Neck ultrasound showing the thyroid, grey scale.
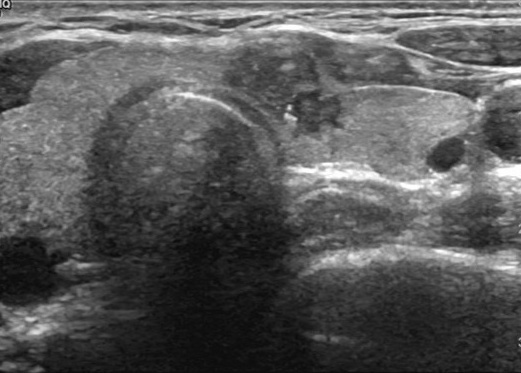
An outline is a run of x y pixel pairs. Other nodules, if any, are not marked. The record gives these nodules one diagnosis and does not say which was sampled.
There are two marked nodules (left to right): 234 60 230 68 232 82 259 109 288 129 309 137 323 137 333 134 344 125 345 114 342 107 330 94 316 67 305 56 282 50 266 50 243 55; 465 143 460 139 451 139 439 142 434 145 427 153 427 161 429 165 437 170 442 171 457 164 462 160 465 153. The diagnosis recorded for this image is malignant.